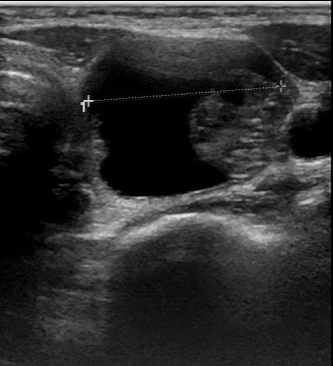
Neck ultrasound showing the thyroid, grey scale.
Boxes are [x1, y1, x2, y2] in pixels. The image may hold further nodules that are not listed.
There is a thyroid nodule at [73, 33, 298, 211]. Cytology from needle biopsy was benign.